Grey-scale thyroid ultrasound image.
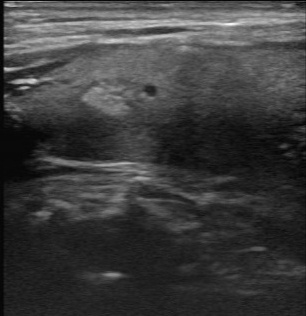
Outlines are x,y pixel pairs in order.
A focal thyroid nodule is seen at [66,99,73,113,86,120,121,121,129,119,141,112,153,102,158,93,156,86,126,76,103,76,75,88]. Its width is about a third of the image's. Biopsy result: malignant.